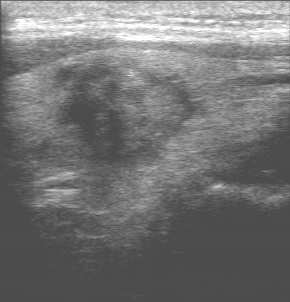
B-mode thyroid ultrasound.
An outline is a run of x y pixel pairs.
Malignant nodule (needle biopsy): 50 74 47 81 63 82 65 91 54 114 54 123 73 123 86 150 111 165 153 160 201 110 187 98 187 84 180 73 170 70 156 76 120 57 65 63.